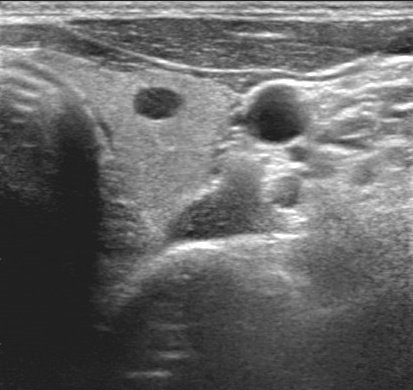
B-mode ultrasound of the thyroid.
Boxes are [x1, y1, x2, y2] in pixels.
Nodule: [130, 87, 184, 121]
Recorded diagnosis: benign